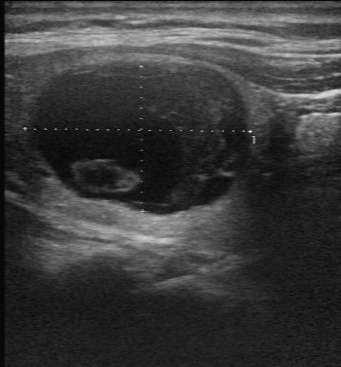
Grey-scale thyroid ultrasound image.
Calipers have been placed.
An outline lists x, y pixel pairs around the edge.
Nodule: [32, 93, 25, 119, 29, 151, 67, 189, 104, 206, 174, 211, 207, 204, 224, 193, 243, 159, 246, 123, 234, 80, 216, 67, 84, 65, 43, 79]
Biopsy result: benign